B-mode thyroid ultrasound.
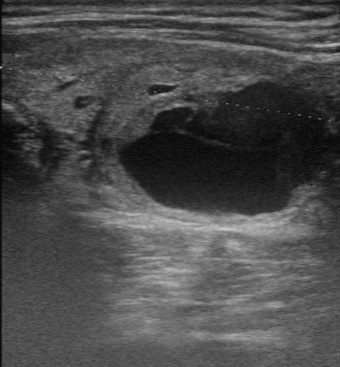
The image carries calipers.
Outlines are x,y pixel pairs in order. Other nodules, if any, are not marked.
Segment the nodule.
[91,119,95,165,115,200,138,212,261,227,280,223,340,186,339,124,314,97,259,67,190,57,136,66,111,80]
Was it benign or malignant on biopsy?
Biopsy result: benign.